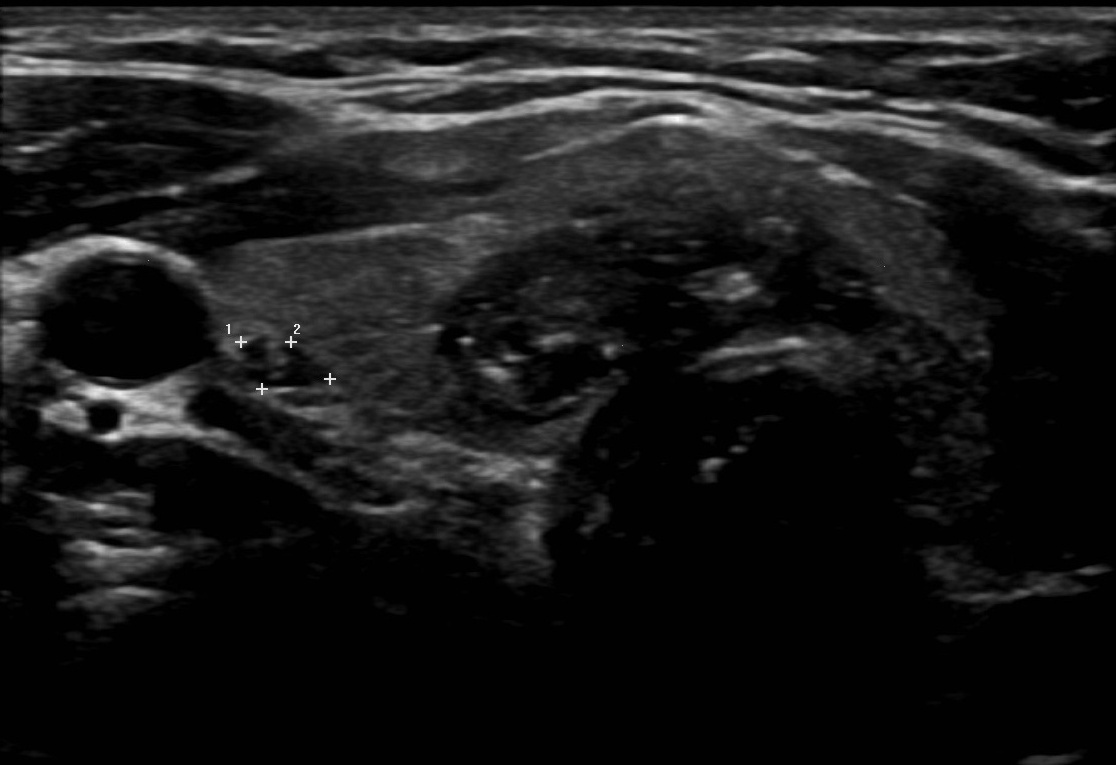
Grey-scale thyroid ultrasound image.
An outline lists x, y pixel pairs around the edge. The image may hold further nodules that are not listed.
{"nodules": [{"outline": [905, 336, 901, 310, 850, 255, 763, 194, 716, 194, 657, 207, 479, 276, 455, 294, 447, 340, 465, 379, 507, 407, 536, 403, 597, 371, 632, 371, 767, 329, 861, 341]}], "biopsy": "malignant"}